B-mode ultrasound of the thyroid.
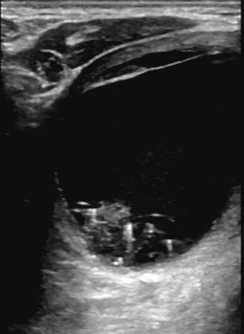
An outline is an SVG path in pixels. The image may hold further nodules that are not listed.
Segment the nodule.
M239 49L206 41L149 42L91 61L62 88L51 109L54 181L71 228L91 258L120 269L173 263L197 245L243 177Z
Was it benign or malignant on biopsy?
Benign.